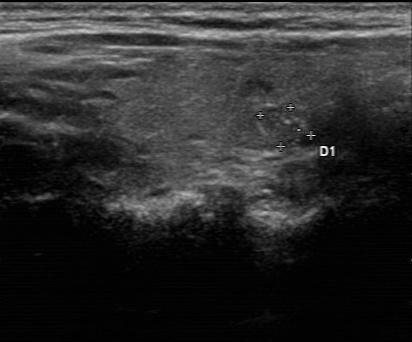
B-mode thyroid ultrasound.
Calipers have been placed.
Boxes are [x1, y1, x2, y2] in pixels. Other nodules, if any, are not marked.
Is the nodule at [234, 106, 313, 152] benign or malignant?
Benign.